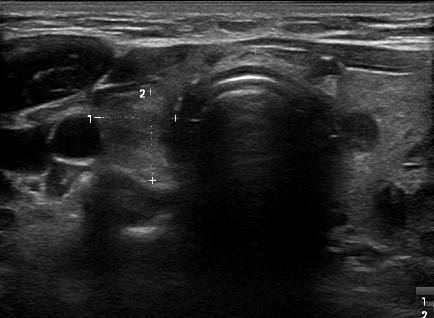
Still image from a thyroid ultrasound examination.
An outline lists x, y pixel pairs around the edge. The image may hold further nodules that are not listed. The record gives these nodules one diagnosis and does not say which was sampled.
{"nodules": [{"outline": [317, 59, 313, 61, 307, 69, 307, 81, 309, 84, 333, 95, 336, 92, 341, 79, 341, 66, 333, 58]}, {"outline": [354, 110, 348, 113, 340, 121, 336, 139, 343, 147, 351, 151, 358, 153, 367, 153, 377, 147, 382, 139, 381, 123, 375, 113, 366, 110]}], "recorded_diagnosis": "benign"}